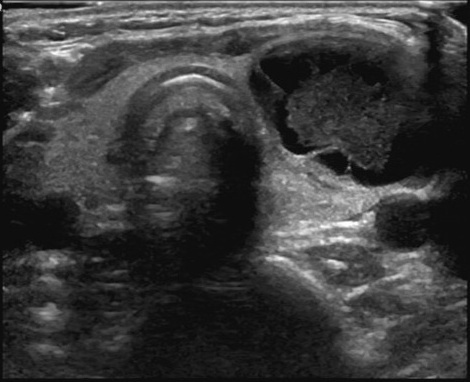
Neck ultrasound showing the thyroid, grey scale.
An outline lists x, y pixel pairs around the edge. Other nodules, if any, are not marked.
{"nodules": [{"outline": [255, 56, 246, 68, 254, 103, 272, 135, 296, 157, 350, 181, 373, 183, 395, 173, 418, 153, 437, 102, 435, 77, 423, 61, 383, 38, 354, 34, 287, 41]}], "biopsy": "benign"}